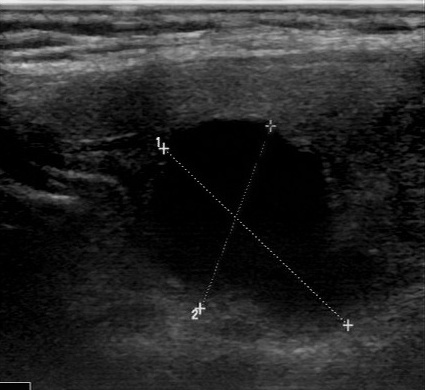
Grey-scale thyroid ultrasound image.
Calipers have been placed.
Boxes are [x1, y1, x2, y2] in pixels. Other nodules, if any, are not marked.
Malignant nodule (needle biopsy): [124, 117, 395, 337].